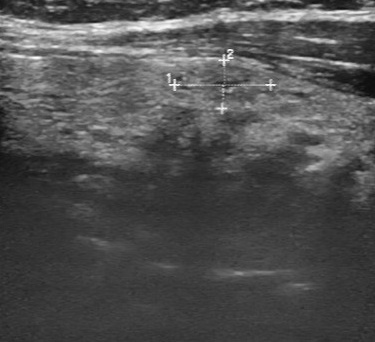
Still image from a thyroid ultrasound examination.
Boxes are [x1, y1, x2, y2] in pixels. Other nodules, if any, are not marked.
{"nodules": [{"box": [174, 60, 271, 111]}], "biopsy": "benign"}